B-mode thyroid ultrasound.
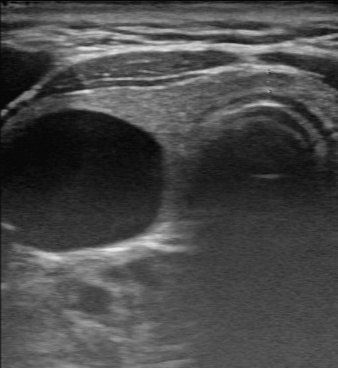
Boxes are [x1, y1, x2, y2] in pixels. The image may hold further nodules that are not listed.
{"nodules": [{"box": [0, 108, 164, 250]}], "biopsy": "benign"}